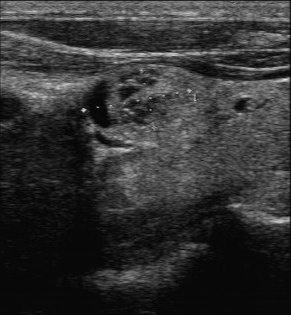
Still image from a thyroid ultrasound examination.
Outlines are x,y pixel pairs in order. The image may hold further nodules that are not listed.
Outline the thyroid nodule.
[196,92,191,81,181,71,139,62,125,64,102,74,88,85,80,100,79,118,87,125,115,131,162,129,179,120,194,107]
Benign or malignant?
Needle biopsy: malignant.